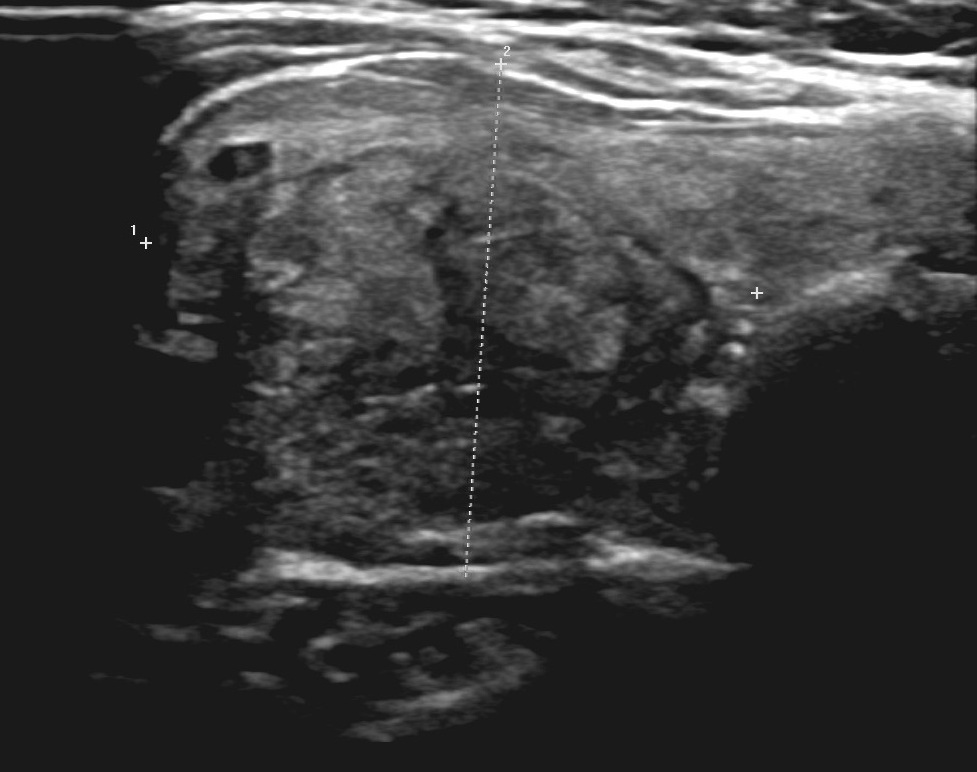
Still image from a thyroid ultrasound examination.
Calipers have been placed.
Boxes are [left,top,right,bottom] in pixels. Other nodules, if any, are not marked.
Biopsy-proven benign nodule at [142,123,744,572]. Its width is about three fifths of the image's.